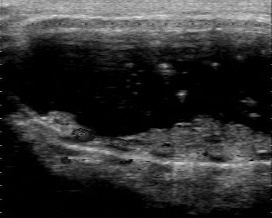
B-mode thyroid ultrasound.
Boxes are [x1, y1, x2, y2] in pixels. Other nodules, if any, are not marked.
Location: [11, 31, 272, 141]
Cytology: benign